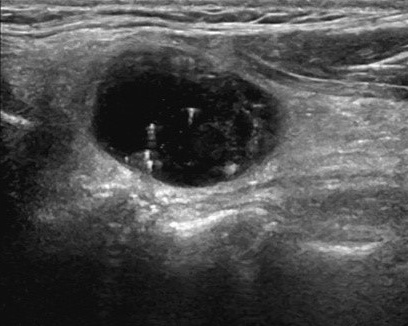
Still image from a thyroid ultrasound examination.
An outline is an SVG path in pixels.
A thyroid nodule, benign on biopsy, at M85 129L88 141L101 154L145 181L210 189L274 156L286 142L289 110L280 96L205 56L168 45L130 44L107 59L95 84Z.